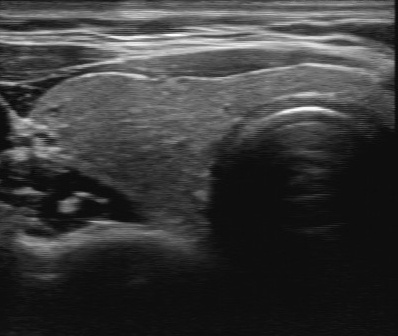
Neck ultrasound showing the thyroid, grey scale.
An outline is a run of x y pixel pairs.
A nodule is marked at 119 158 118 170 130 180 171 203 188 217 194 214 204 170 204 159 197 145 175 137 163 138 144 143. Its width is about a fifth of the image's. It was benign on biopsy.